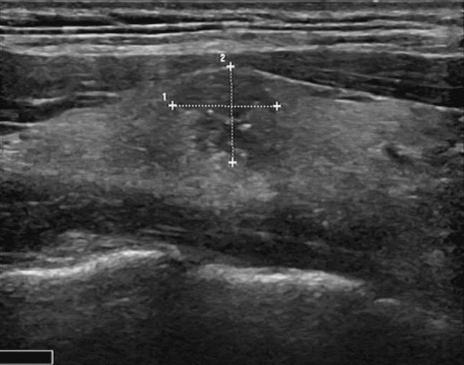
Neck ultrasound showing the thyroid, grey scale.
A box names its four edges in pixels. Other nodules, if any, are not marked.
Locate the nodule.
left=166, top=65, right=282, bottom=163
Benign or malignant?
Malignant.